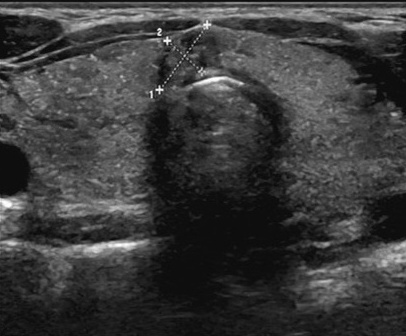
B-mode ultrasound of the thyroid.
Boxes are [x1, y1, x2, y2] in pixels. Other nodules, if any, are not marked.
{"nodules": [{"box": [148, 24, 226, 94]}], "biopsy": "malignant"}